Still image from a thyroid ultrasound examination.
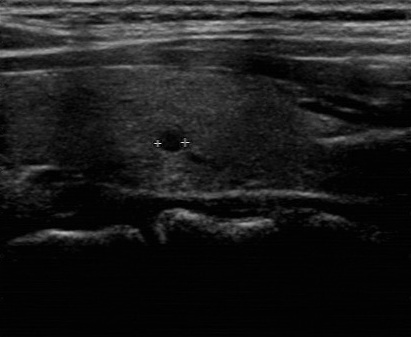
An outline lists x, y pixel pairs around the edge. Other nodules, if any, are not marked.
{"nodules": [{"outline": [177, 125, 160, 130, 157, 136, 157, 144, 162, 151, 175, 153, 184, 148, 187, 139, 184, 132]}], "recorded_diagnosis": "benign"}